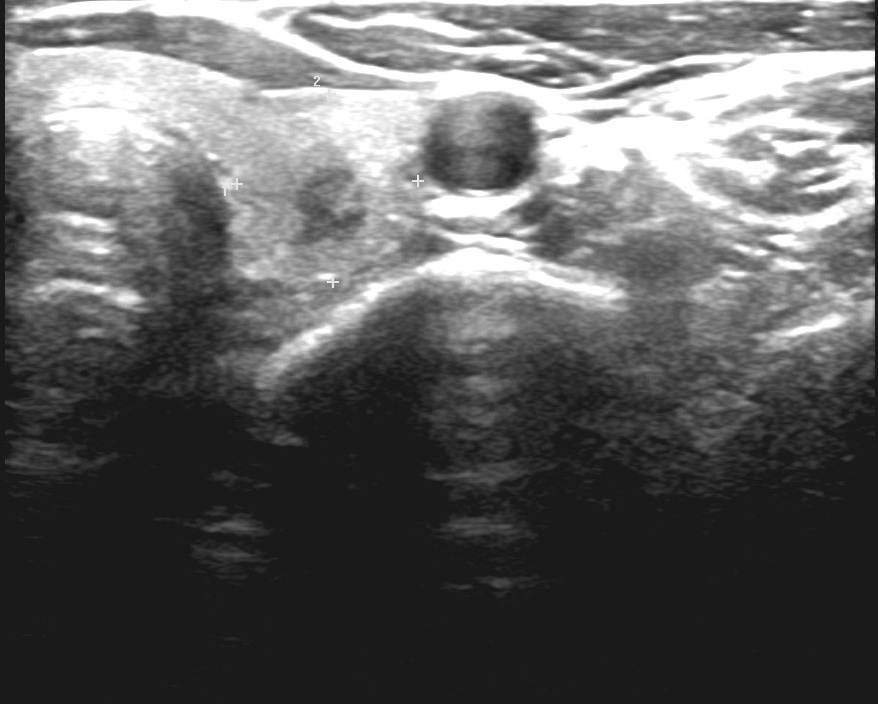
B-mode thyroid ultrasound.
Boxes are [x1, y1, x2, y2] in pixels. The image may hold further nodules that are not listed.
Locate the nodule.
[291, 161, 373, 244]
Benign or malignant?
Recorded diagnosis: malignant.